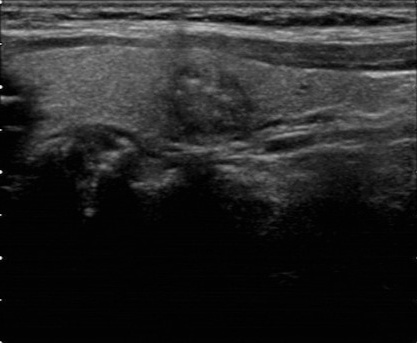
Neck ultrasound showing the thyroid, grey scale.
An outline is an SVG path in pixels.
Finding: The nodule is at M245 74L214 54L173 59L164 64L158 74L156 107L162 119L166 141L179 144H222L250 139L256 108L248 91Z.
Biopsy outcome: malignant.